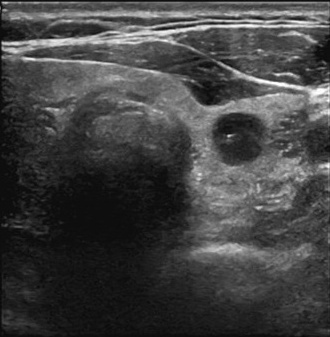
B-mode ultrasound of the thyroid.
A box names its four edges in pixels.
Location: left=211, top=110, right=269, bottom=169
Cytology: benign